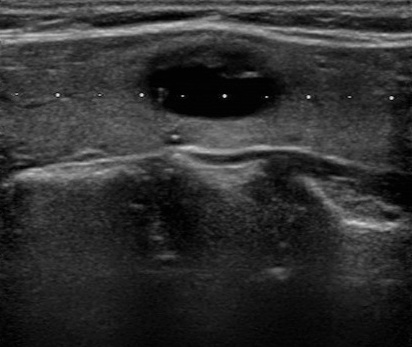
Still image from a thyroid ultrasound examination.
Calipers are visible.
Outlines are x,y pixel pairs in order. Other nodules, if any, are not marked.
Thyroid nodule: [136,78,152,107,188,119,232,121,272,117,280,110,287,92,282,75,258,47,219,37,203,37,195,43,150,53]. Benign on needle biopsy.